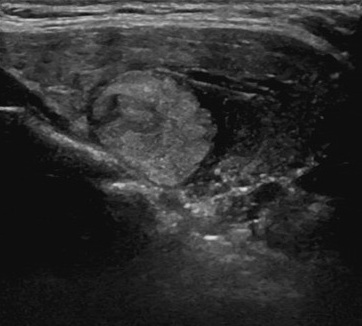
Thyroid sonogram, B-mode.
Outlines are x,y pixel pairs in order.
Nodule: [113,71,89,104,98,141,113,159,148,183,178,188,214,147,217,135,212,118,202,105,188,97,160,69]
Biopsy result: malignant